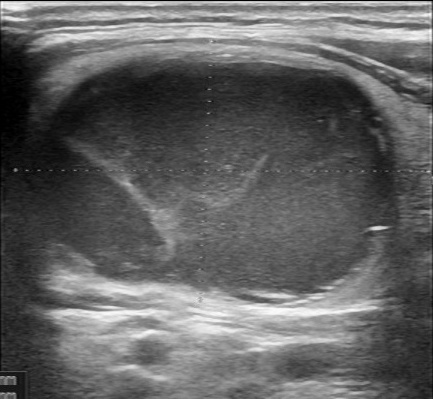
Grey-scale thyroid ultrasound image.
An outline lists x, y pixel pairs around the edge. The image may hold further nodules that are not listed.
{"nodules": [{"outline": [16, 141, 17, 186, 74, 263, 100, 278, 227, 302, 291, 302, 350, 285, 387, 239, 398, 198, 392, 138, 366, 82, 345, 68, 266, 48, 180, 43, 87, 60, 48, 84]}], "biopsy": "benign"}